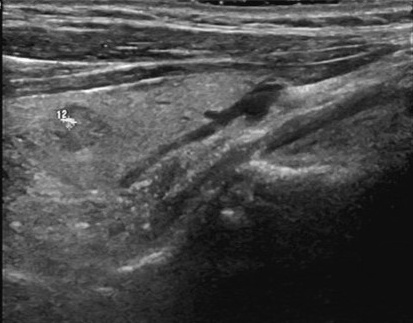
Neck ultrasound showing the thyroid, grey scale.
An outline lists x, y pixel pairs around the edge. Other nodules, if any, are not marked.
{"nodules": [{"outline": [38, 129, 60, 150, 74, 154, 93, 149, 114, 130, 109, 117, 76, 102, 65, 102, 55, 106, 47, 117, 39, 117]}], "biopsy": "benign"}